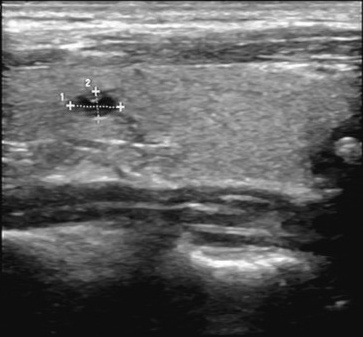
B-mode thyroid ultrasound.
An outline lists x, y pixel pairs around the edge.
Biopsy-proven benign nodule at [131, 96, 127, 90, 120, 86, 93, 87, 85, 91, 77, 91, 65, 97, 64, 105, 69, 111, 75, 114, 95, 120, 101, 120, 111, 116, 118, 111, 120, 107, 130, 101].